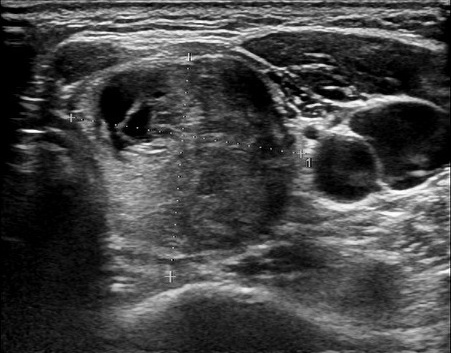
Thyroid sonogram, B-mode.
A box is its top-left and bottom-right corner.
Finding: There is a thyroid nodule at (88, 58), (295, 259). Its width is about half of the image's.
Biopsy outcome: benign.